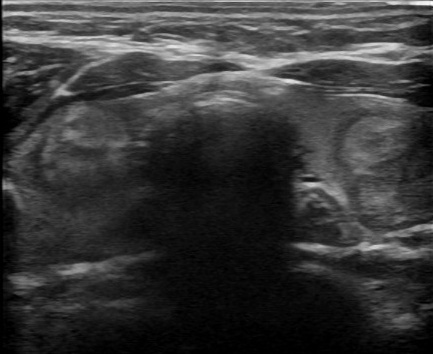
Thyroid sonogram, B-mode.
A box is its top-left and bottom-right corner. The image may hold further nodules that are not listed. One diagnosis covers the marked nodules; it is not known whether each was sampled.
Two nodules are marked, from left to right: (33, 101), (137, 197); (335, 108), (433, 233). The diagnosis recorded for this image is benign.